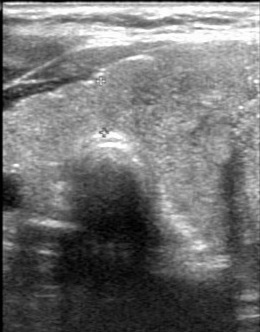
B-mode thyroid ultrasound.
The image carries calipers.
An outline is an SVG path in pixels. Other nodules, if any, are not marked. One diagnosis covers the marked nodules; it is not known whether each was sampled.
One lobed outline is marked, which may hold touching nodules: M168 63L153 52L121 56L90 73L85 80L17 98L3 125L4 143L13 162L55 178L76 143L88 136L122 134L136 144L147 143L159 133L169 109Z. The diagnosis recorded for this image is malignant.